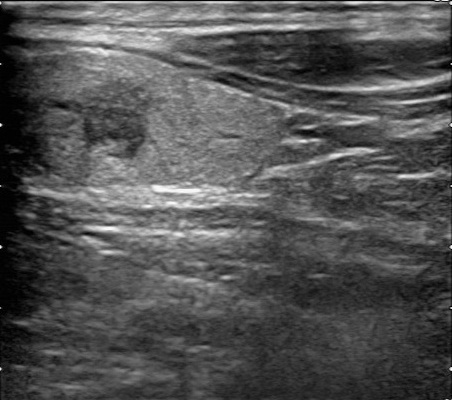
Grey-scale thyroid ultrasound image.
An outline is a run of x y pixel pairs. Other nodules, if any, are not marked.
Location: 111 71 85 85 79 92 80 137 84 151 93 157 108 161 134 160 151 121 152 95 145 80 131 73
Cytology: malignant